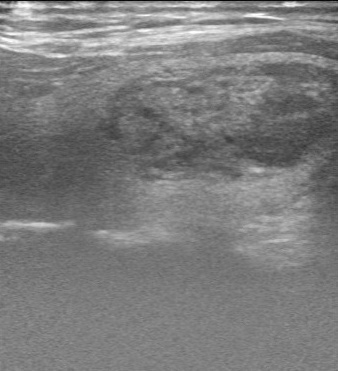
Neck ultrasound showing the thyroid, grey scale.
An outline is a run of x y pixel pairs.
A focal thyroid nodule is seen at 338 81 333 66 322 62 167 64 115 85 93 133 107 156 141 183 212 188 264 180 338 150. Biopsy result: benign.